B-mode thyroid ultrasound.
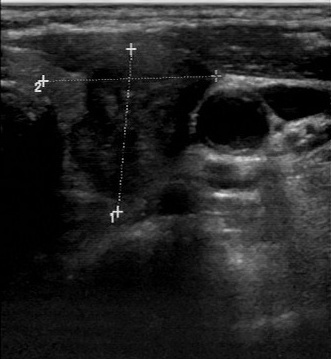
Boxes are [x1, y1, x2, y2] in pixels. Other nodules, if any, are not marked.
Ultrasound: A focal thyroid nodule is seen at [68, 57, 215, 204].
Biopsy: malignant.